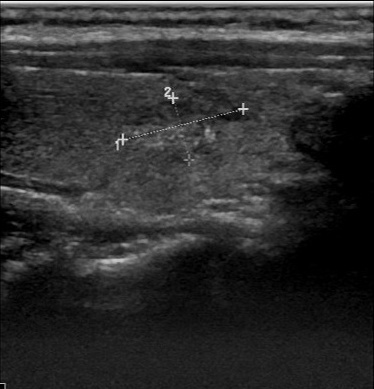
B-mode ultrasound of the thyroid.
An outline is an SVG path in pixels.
A nodule is marked at M254 118L250 112L242 110L226 90L209 85L191 86L178 94L156 101L127 106L119 113L123 134L132 146L148 160L165 168L185 166L206 157L219 147L228 124H249Z. Malignant on needle biopsy.